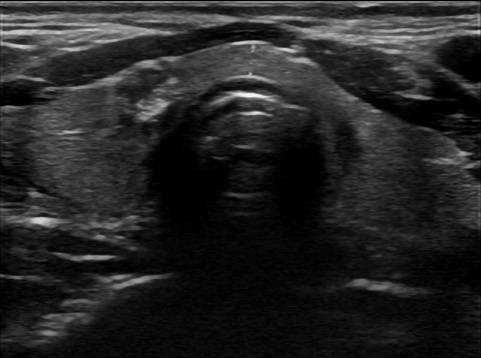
B-mode ultrasound of the thyroid.
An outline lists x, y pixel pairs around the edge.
Finding: A focal thyroid nodule is seen at [173, 69, 145, 69, 124, 78, 116, 86, 112, 96, 112, 113, 117, 126, 126, 134, 141, 138, 157, 134, 173, 124, 182, 114, 187, 101, 188, 89, 181, 76].
Biopsy outcome: malignant.